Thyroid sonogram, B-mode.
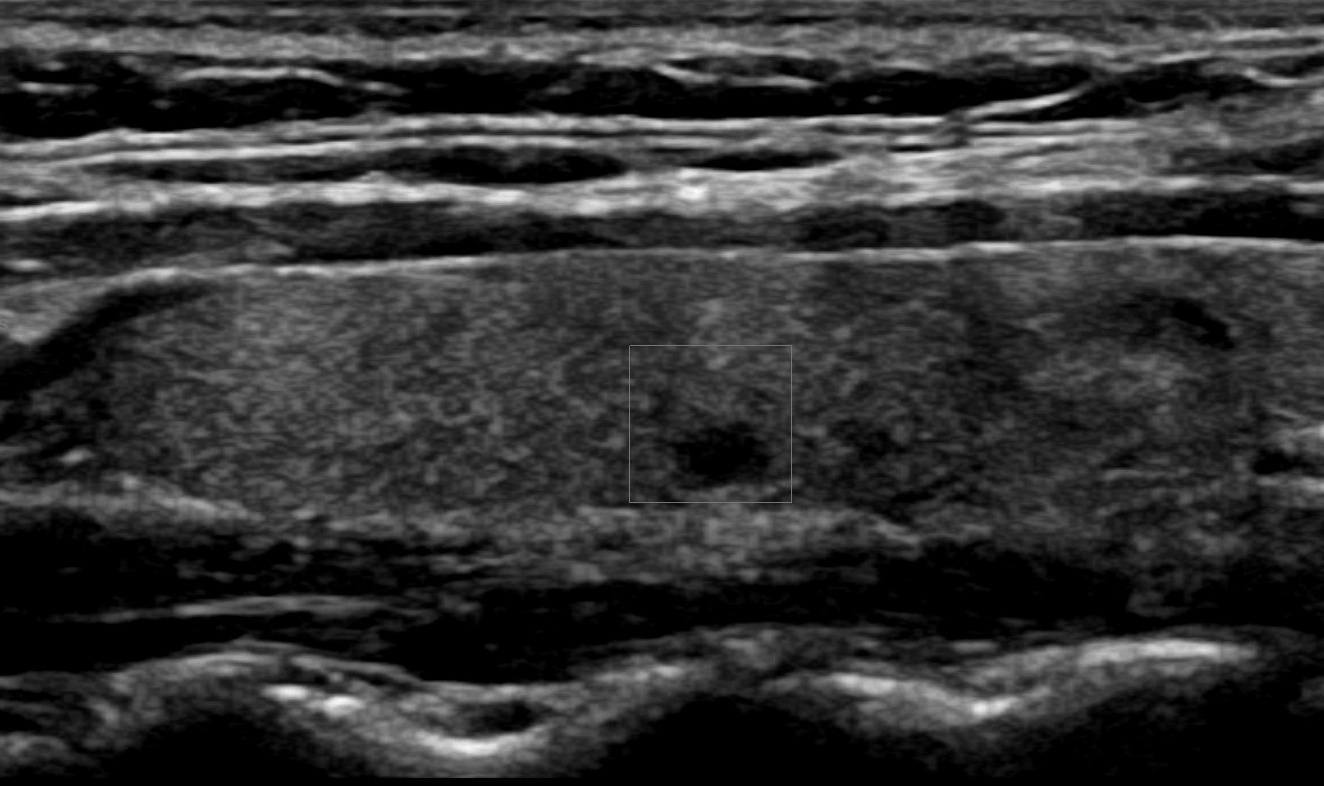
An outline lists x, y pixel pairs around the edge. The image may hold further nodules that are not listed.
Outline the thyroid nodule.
[752, 420, 733, 420, 667, 435, 676, 485, 688, 495, 767, 478, 774, 455, 767, 438]
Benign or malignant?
Recorded diagnosis: malignant.